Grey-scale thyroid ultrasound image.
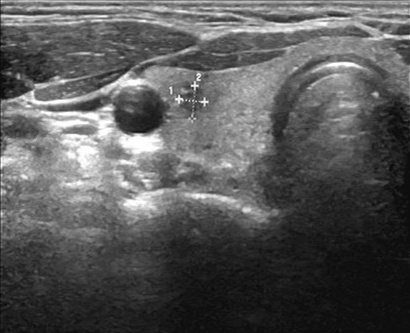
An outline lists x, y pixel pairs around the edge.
Nodule: [184, 82, 178, 89, 177, 104, 180, 110, 186, 116, 195, 118, 205, 108, 207, 102, 207, 93, 206, 90, 197, 83]
Recorded diagnosis: malignant